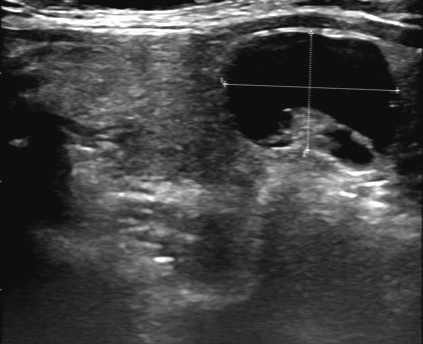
B-mode thyroid ultrasound.
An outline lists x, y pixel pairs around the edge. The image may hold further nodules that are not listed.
Finding: The nodule is at [230, 63, 222, 78, 221, 96, 227, 119, 240, 132, 282, 153, 308, 153, 334, 164, 380, 163, 399, 124, 397, 75, 382, 47, 358, 38, 289, 31, 255, 38]. It spans about two fifths of the image width.
Biopsy outcome: benign.